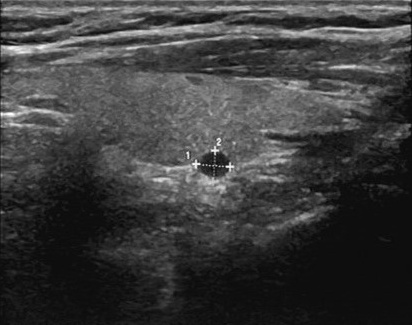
Thyroid sonogram, B-mode.
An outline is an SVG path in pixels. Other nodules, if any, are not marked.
The nodule is at M220 150L207 151L204 154L198 165L201 174L212 179L222 178L230 168L231 159Z. It is recorded as benign.